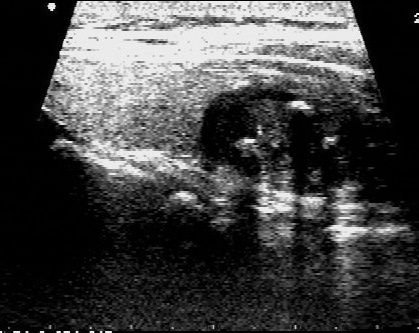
Neck ultrasound showing the thyroid, grey scale.
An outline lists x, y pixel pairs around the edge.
A thyroid nodule, malignant on biopsy, at [205, 104, 199, 133, 192, 147, 200, 158, 199, 169, 213, 173, 230, 167, 265, 188, 312, 197, 333, 192, 344, 153, 343, 129, 317, 99, 276, 83, 254, 81, 216, 92].